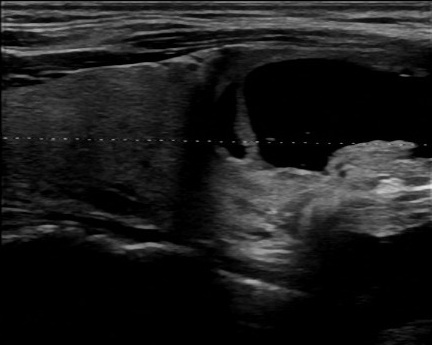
Neck ultrasound showing the thyroid, grey scale.
The image carries calipers.
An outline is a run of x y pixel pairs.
Findings: Thyroid nodule: 212 106 212 127 219 143 272 170 333 171 432 158 432 82 361 56 286 57 244 68 227 80.
Cytology: benign.